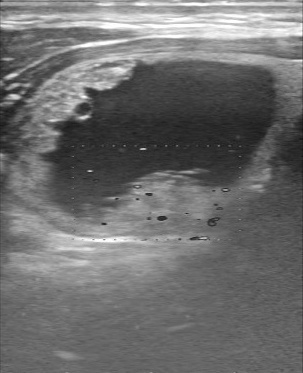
Neck ultrasound showing the thyroid, grey scale.
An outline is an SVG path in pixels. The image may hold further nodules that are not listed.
A thyroid nodule, benign on biopsy, at M287 68L263 54L209 48L74 62L43 77L5 121L0 189L28 220L54 236L180 246L229 229L270 181L291 101Z.